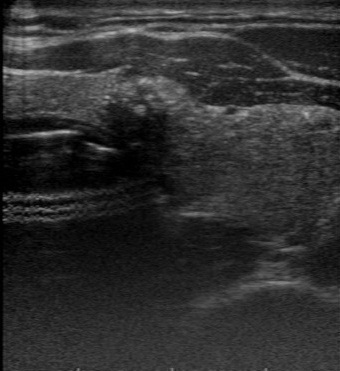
Still image from a thyroid ultrasound examination.
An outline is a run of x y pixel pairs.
The nodule is at 108 86 96 111 105 135 113 143 126 150 129 166 140 174 152 174 163 169 172 124 169 107 163 94 153 83 136 81. Its width is about a fifth of the image's. Needle biopsy: malignant.